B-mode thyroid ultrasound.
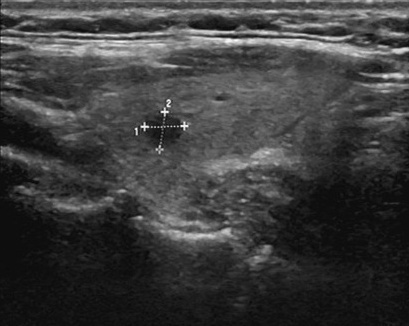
Calipers have been placed.
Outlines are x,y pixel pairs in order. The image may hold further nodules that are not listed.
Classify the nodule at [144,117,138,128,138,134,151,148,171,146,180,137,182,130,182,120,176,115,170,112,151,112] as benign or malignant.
Benign.